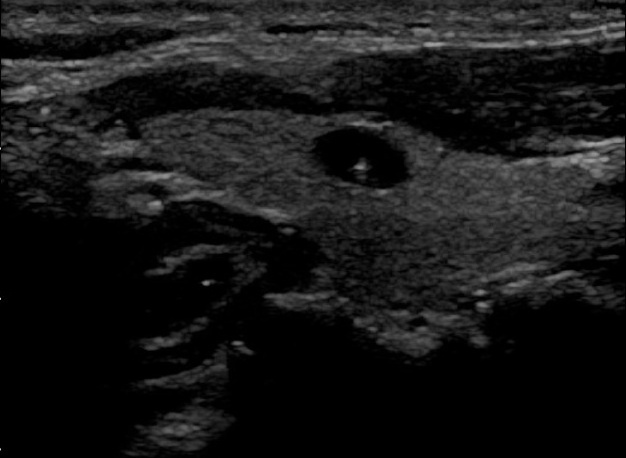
Thyroid sonogram, B-mode.
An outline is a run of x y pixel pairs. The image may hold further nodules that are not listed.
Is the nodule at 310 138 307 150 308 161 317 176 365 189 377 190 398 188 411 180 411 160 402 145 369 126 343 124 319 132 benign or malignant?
It was malignant on biopsy.